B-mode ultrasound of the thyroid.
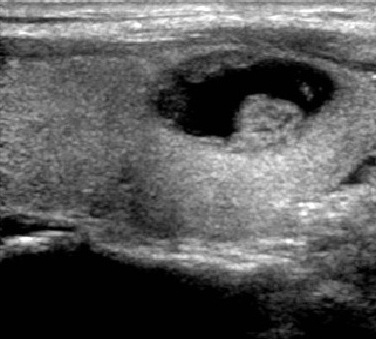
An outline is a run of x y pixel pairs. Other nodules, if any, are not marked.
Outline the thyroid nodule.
145 101 182 135 247 145 322 112 335 99 341 81 301 58 266 49 218 48 185 59 154 76
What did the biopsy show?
Cytology from needle biopsy was benign.